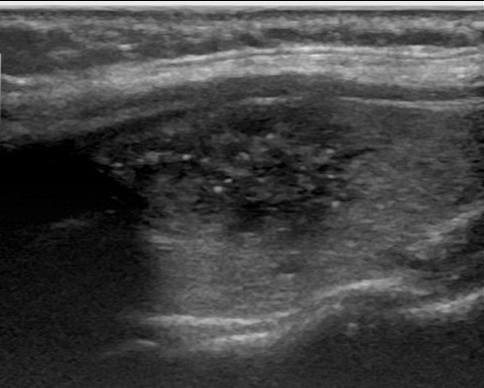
Grey-scale thyroid ultrasound image.
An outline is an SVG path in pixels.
Findings: There is a thyroid nodule at M381 159L376 134L357 119L277 100L188 105L71 133L74 151L126 225L214 247L303 251L350 220L370 193Z.
Cytology: malignant.